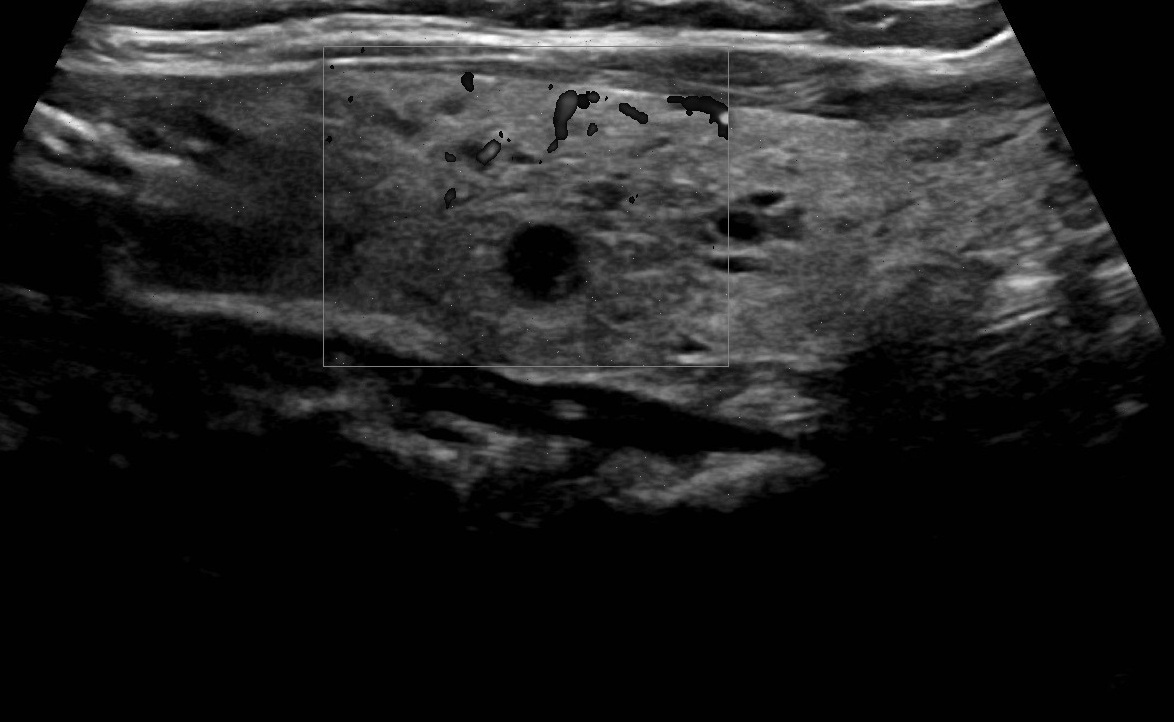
Still image from a thyroid ultrasound examination.
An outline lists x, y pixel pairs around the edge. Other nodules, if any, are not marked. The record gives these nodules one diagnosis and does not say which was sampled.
Findings: There are two marked nodules (left to right): [561, 218, 507, 226, 497, 247, 507, 297, 530, 309, 588, 299, 593, 264, 576, 228]; [805, 216, 785, 188, 747, 188, 714, 196, 675, 213, 665, 238, 677, 265, 709, 277, 750, 277, 800, 242].
Recorded diagnosis: malignant, recorded for the image as a whole.